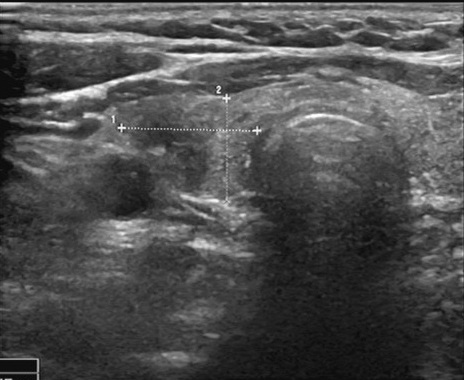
B-mode thyroid ultrasound.
The image carries calipers.
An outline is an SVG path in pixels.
Thyroid nodule: M136 123L130 133L133 142L151 154L162 174L173 185L182 188L197 189L208 179L212 163V136L210 129L206 125L178 111L157 113Z. Biopsy result: benign.